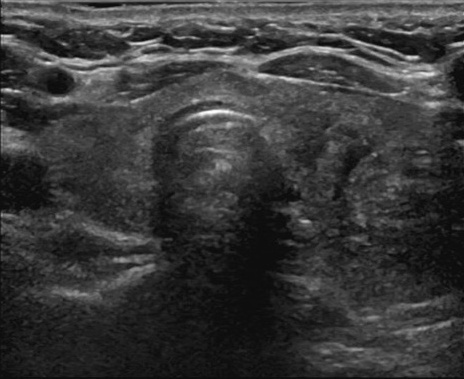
Grey-scale thyroid ultrasound image.
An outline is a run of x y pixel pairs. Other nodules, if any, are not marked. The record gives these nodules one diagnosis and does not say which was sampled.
One lobed outline is marked, which may hold touching nodules: 287 142 286 156 305 183 325 185 342 194 348 214 370 231 422 235 452 216 451 173 445 161 431 152 405 147 374 149 360 130 336 118 302 126. The diagnosis recorded for this image is benign.